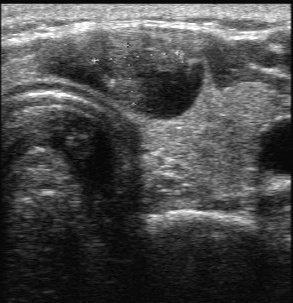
Still image from a thyroid ultrasound examination.
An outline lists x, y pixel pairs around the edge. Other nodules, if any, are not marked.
{"nodules": [{"outline": [42, 53, 47, 65, 142, 114, 176, 117, 197, 107, 203, 84, 202, 53, 191, 39, 160, 28, 68, 32, 51, 37]}], "biopsy": "benign"}